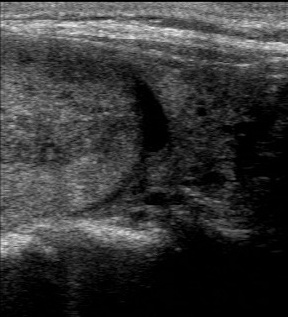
Thyroid sonogram, B-mode.
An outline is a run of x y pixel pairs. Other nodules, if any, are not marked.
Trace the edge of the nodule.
0 37 0 233 36 219 80 216 103 208 124 191 138 165 142 127 127 88 104 62 73 49
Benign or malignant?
Benign.